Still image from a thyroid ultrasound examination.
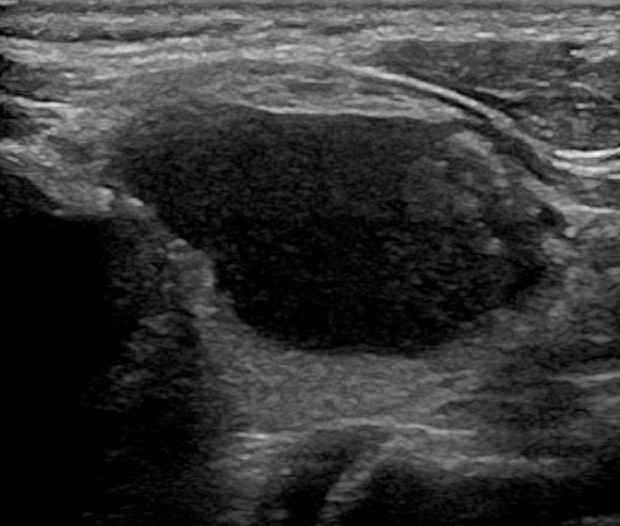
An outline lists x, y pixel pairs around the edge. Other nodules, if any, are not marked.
A thyroid nodule, benign on biopsy, at [96, 166, 179, 239, 222, 309, 310, 354, 442, 358, 564, 282, 572, 261, 560, 202, 528, 162, 454, 119, 184, 93, 126, 111].